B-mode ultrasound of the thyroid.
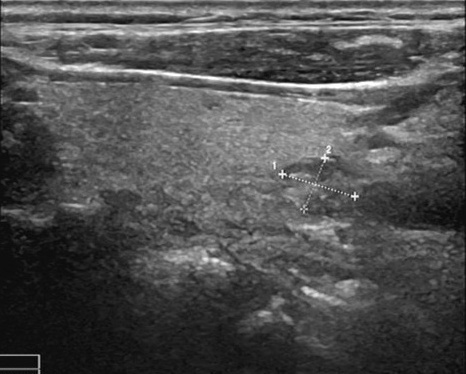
Calipers have been placed.
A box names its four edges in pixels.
nodule: left=283, top=155, right=357, bottom=215
biopsy: benign